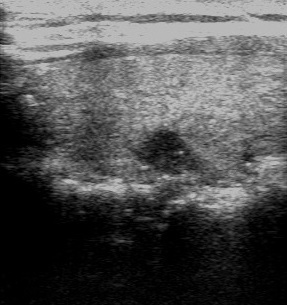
B-mode thyroid ultrasound.
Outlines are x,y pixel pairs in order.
A thyroid nodule, malignant on biopsy, at [125,146,143,165,166,176,178,178,194,173,201,168,195,151,186,141,183,135,163,126,152,130,143,127,140,137].